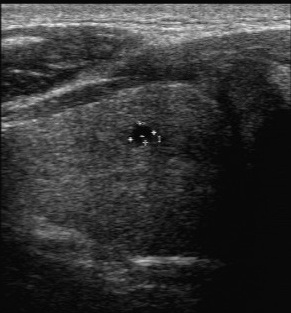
Neck ultrasound showing the thyroid, grey scale.
Calipers are visible.
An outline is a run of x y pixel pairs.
A small thyroid nodule at 128 131 128 140 136 144 148 145 155 141 153 127 147 124 138 122 134 124, recorded as benign.